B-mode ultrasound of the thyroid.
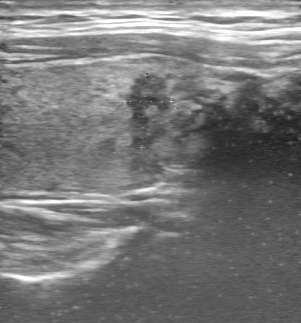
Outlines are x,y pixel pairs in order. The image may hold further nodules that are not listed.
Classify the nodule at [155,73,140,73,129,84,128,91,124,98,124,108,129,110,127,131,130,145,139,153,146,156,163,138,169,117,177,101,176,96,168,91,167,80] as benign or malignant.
Cytology from needle biopsy was malignant.